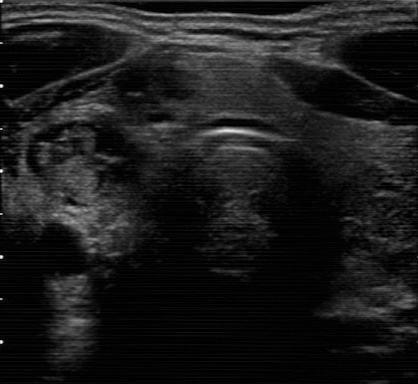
Neck ultrasound showing the thyroid, grey scale.
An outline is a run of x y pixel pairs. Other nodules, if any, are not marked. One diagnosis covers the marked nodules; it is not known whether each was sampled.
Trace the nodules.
One lobed outline is marked, which may hold touching nodules: 193 53 152 47 112 67 103 90 91 93 91 101 104 108 90 106 78 116 29 132 23 168 49 204 73 218 132 204 149 190 147 175 157 154 137 136 178 119 198 97 205 73.
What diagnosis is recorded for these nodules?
The diagnosis recorded for this image is malignant.